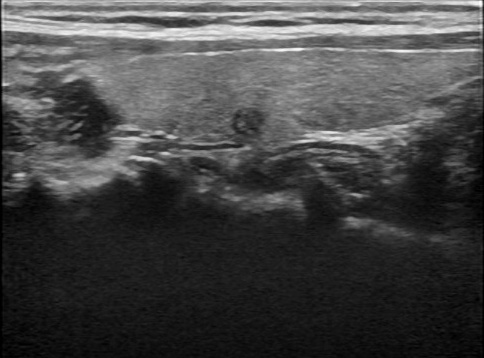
Neck ultrasound showing the thyroid, grey scale.
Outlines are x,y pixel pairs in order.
A nodule is marked at [240,106,234,112,231,121,236,133,245,142,255,142,264,138,267,133,266,124,271,115,260,107]. The diagnosis on record is malignant.